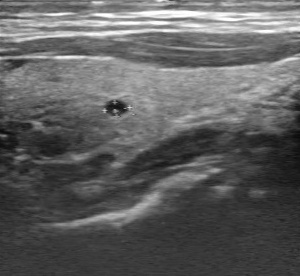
Thyroid ultrasound.
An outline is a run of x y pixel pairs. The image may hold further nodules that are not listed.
There is a thyroid nodule at 105 102 104 108 105 112 110 116 118 119 123 119 128 115 130 111 128 104 117 98 111 98. It is recorded as benign.